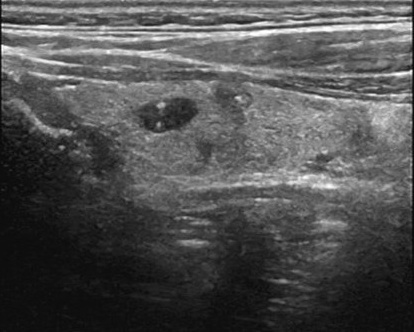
B-mode thyroid ultrasound.
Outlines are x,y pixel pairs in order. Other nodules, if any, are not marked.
The nodule is at [132,110,146,134,158,136,168,134,191,124,200,114,198,104,192,98,186,95,156,96,143,102]. Needle biopsy: malignant.